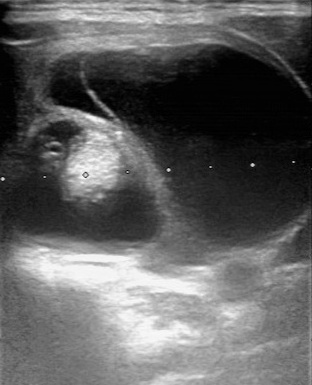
Thyroid sonogram, B-mode.
Calipers have been placed.
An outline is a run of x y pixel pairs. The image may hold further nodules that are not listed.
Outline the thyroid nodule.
312 98 280 68 216 41 63 54 40 93 54 109 23 137 25 153 2 197 2 214 18 238 216 254 267 245 312 214
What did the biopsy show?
Benign.